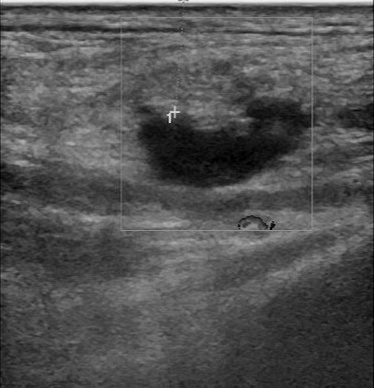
Still image from a thyroid ultrasound examination.
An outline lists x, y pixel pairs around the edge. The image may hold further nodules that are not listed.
{"nodules": [{"outline": [330, 76, 307, 63, 262, 54, 185, 58, 144, 72, 128, 93, 128, 130, 147, 180, 211, 193, 239, 188, 315, 155, 332, 121, 337, 93]}], "biopsy": "malignant"}